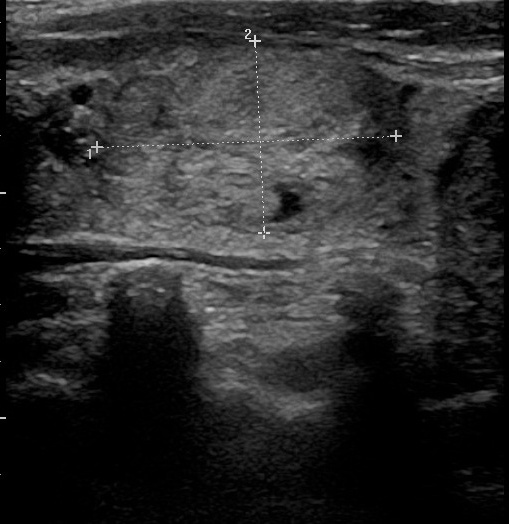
B-mode thyroid ultrasound.
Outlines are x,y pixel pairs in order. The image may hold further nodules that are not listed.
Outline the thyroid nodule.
[415,92,364,63,291,46,158,66,132,77,116,94,102,152,104,184,123,210,164,231,247,238,335,225,374,202,400,163]
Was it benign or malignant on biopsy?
Needle biopsy: benign.